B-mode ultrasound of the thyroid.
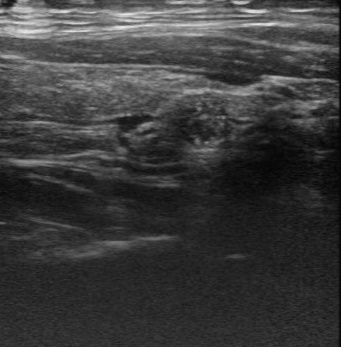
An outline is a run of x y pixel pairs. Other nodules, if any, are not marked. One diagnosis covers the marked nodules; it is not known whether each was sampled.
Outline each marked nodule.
A lobed area that may be several touching nodules is marked at 232 104 217 93 202 91 176 97 157 115 122 114 113 119 114 152 131 162 162 167 179 163 186 150 219 151 230 147 236 132.
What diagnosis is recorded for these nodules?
One diagnosis is recorded for this image: malignant.